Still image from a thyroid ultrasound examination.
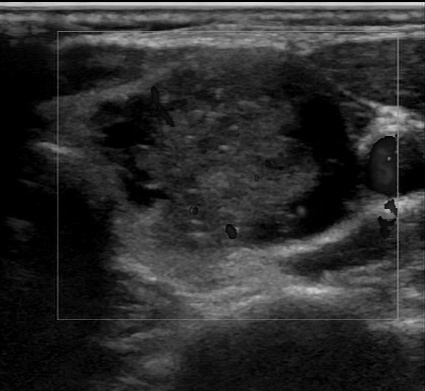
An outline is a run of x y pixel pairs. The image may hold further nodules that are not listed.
nodule: 88 110 88 132 121 201 150 230 184 249 250 252 283 244 365 210 365 169 349 113 331 87 295 64 196 53 102 95
biopsy: benign